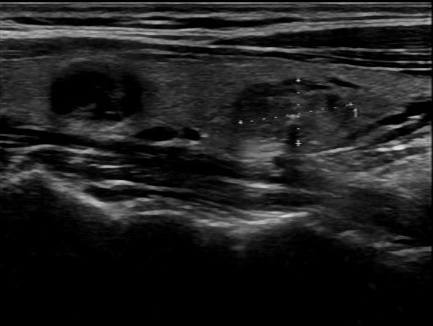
Thyroid sonogram, B-mode.
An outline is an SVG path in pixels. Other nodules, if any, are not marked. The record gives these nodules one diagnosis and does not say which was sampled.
nodule 1: M49 75V102L59 112L92 119H129L137 114L141 83L137 75L129 69L111 65L68 63L60 65Z
nodule 2: M352 104L342 92L299 81L268 83L240 90L221 100L208 123L206 134L217 146L234 153L312 157L335 151L345 143L352 124Z
diagnosis: benign (for the image as a whole)